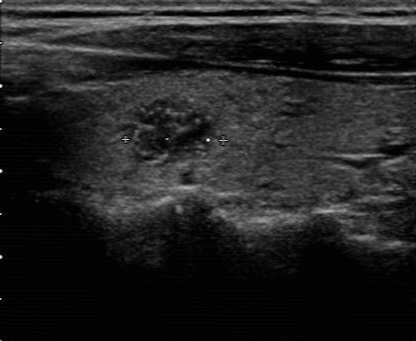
Neck ultrasound showing the thyroid, grey scale.
Calipers are visible.
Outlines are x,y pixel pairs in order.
A thyroid nodule, malignant on biopsy, at [128,110,124,121,124,139,137,163,156,168,180,165,208,155,218,139,221,127,219,107,201,95,160,90,138,101]. Its width is about a quarter of the image's.